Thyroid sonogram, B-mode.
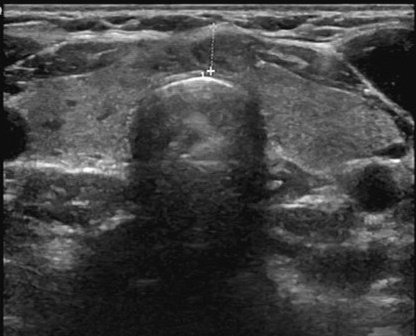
The image carries calipers.
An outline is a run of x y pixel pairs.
A thyroid nodule, benign on biopsy, at 190 47 191 59 206 74 222 76 237 75 252 68 268 50 263 38 244 30 217 30 205 37 192 40. It spans about a fifth of the image width.